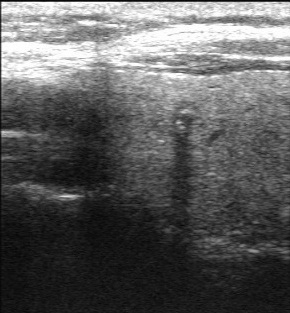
B-mode thyroid ultrasound.
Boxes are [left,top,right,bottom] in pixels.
Findings: Thyroid nodule: [168,101,206,153]. It spans about an eighth of the image width.
Cytology: malignant.